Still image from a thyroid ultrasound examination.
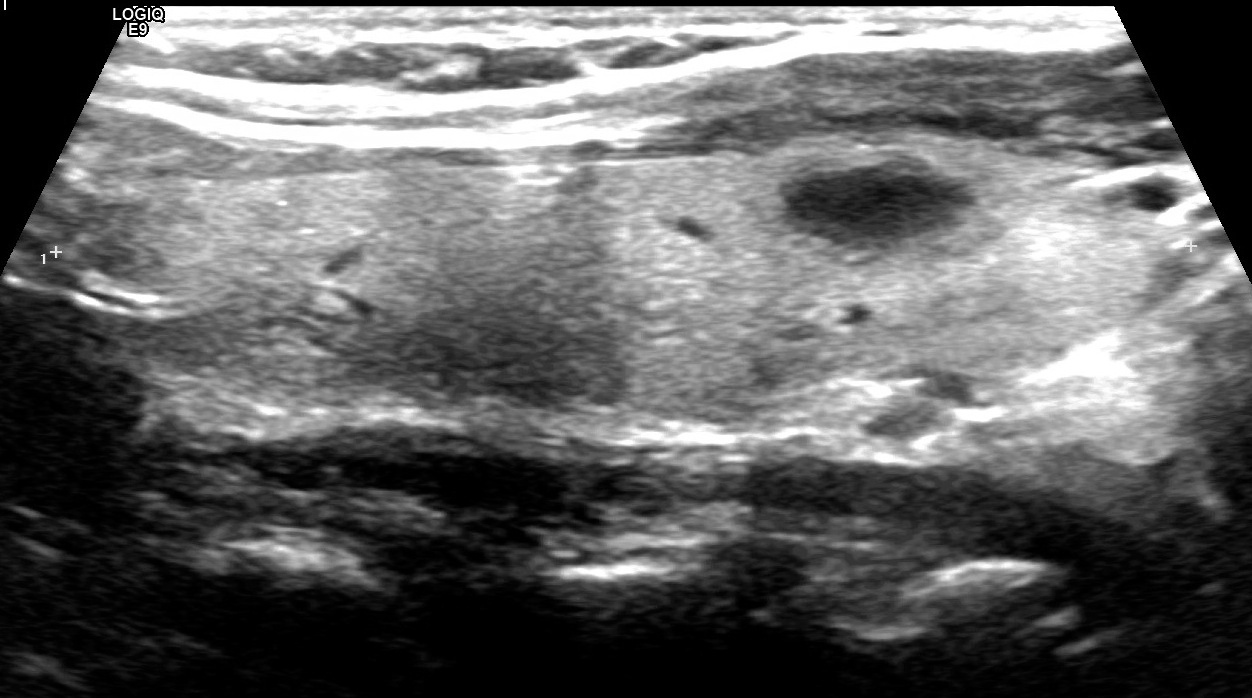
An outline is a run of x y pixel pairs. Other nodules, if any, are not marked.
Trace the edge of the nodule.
777 219 862 267 893 260 965 220 978 201 970 182 940 167 915 145 851 140 791 158 779 181
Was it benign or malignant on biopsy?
Benign.